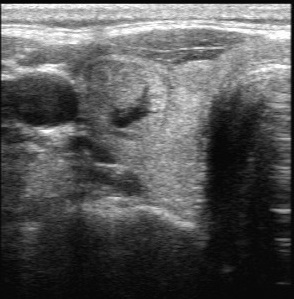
B-mode thyroid ultrasound.
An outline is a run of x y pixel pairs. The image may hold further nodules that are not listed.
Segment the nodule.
107 50 88 59 80 76 79 127 87 138 99 147 140 147 162 131 169 103 168 75 155 60 140 52
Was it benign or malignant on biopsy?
Biopsy result: benign.